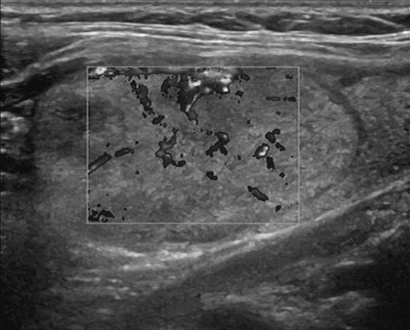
Ultrasound image of the thyroid gland.
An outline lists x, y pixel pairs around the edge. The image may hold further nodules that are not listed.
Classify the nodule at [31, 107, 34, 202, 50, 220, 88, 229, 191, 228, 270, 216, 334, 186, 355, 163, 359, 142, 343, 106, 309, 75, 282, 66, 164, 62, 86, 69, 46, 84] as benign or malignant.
Benign on needle biopsy.